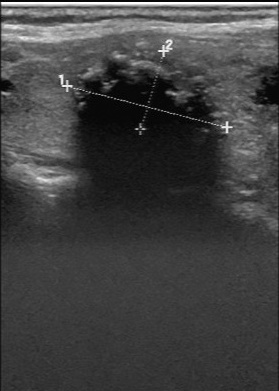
Still image from a thyroid ultrasound examination.
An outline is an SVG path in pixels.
Findings: Thyroid nodule: M68 86L74 106L96 122L170 146L213 152L226 144L232 115L221 76L199 55L167 41L145 37L121 45L74 74Z.
Cytology: malignant.